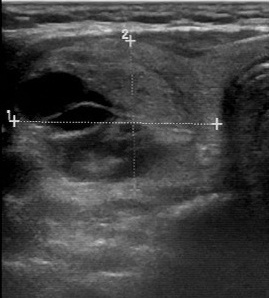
Thyroid sonogram, B-mode.
Calipers are visible.
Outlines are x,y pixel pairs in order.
Thyroid nodule: [195,113,183,89,166,70,166,63,127,42,75,45,27,66,16,99,15,146,25,172,63,189,134,184,159,178,185,158,196,136]. Its width is about two thirds of the image's. It was benign on biopsy.